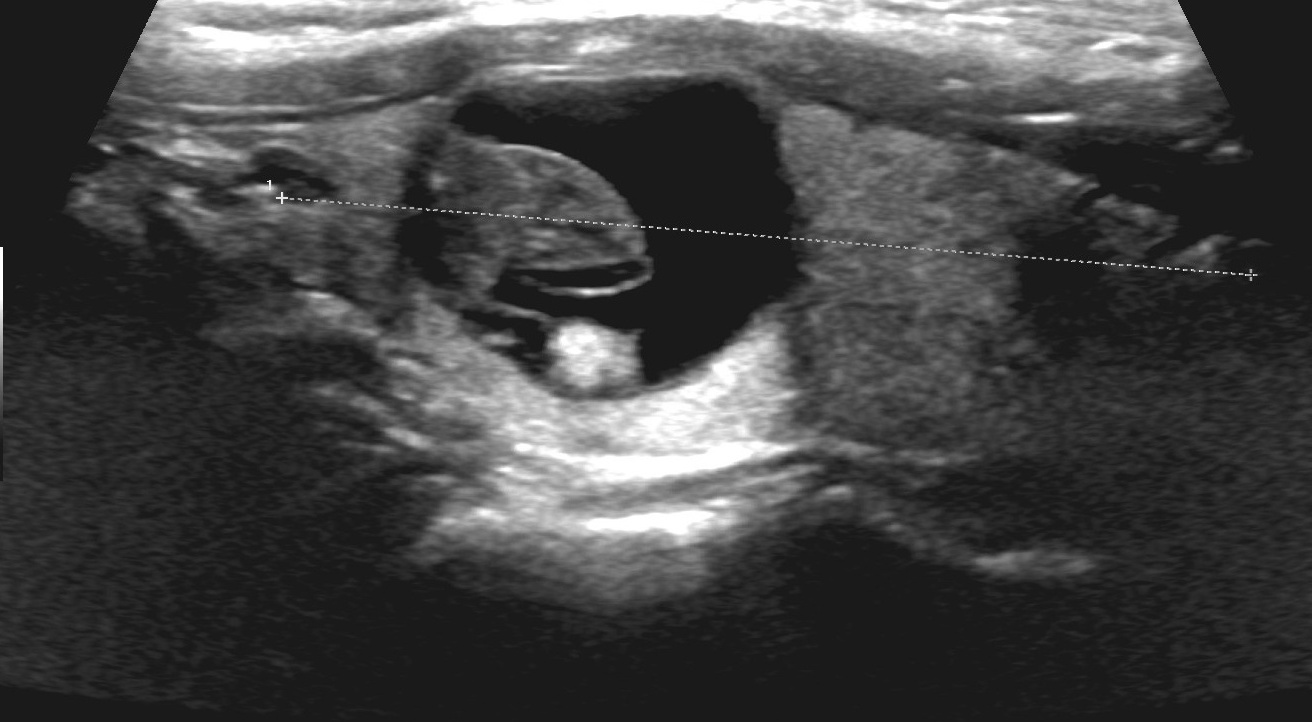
B-mode ultrasound of the thyroid.
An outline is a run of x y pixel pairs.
A nodule is marked at 412 137 397 220 420 290 496 362 554 399 640 398 719 358 797 293 818 251 791 138 771 100 744 79 483 69 444 86. Needle biopsy: benign.